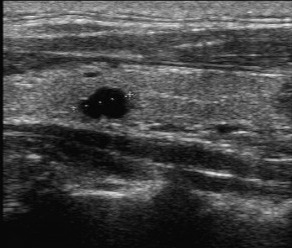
Still image from a thyroid ultrasound examination.
Calipers are visible.
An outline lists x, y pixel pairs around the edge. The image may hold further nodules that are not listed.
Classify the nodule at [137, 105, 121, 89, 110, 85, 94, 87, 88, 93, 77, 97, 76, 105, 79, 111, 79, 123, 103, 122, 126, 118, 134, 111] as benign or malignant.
Biopsy result: benign.